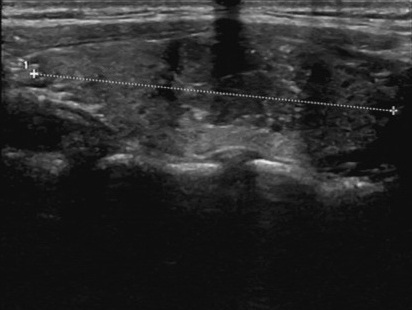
Still image from a thyroid ultrasound examination.
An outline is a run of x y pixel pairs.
Nodule: 154 46 141 97 132 103 153 133 181 134 183 125 196 123 270 145 284 143 302 173 345 195 400 185 402 86 394 64 349 46 242 32 176 34
Biopsy result: malignant